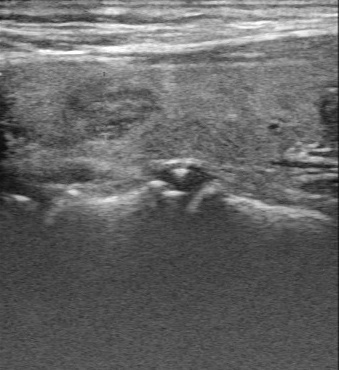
Grey-scale thyroid ultrasound image.
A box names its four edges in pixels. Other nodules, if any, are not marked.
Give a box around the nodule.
left=51, top=70, right=171, bottom=142
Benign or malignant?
Benign.